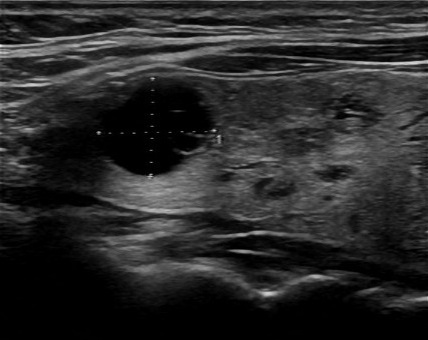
B-mode thyroid ultrasound.
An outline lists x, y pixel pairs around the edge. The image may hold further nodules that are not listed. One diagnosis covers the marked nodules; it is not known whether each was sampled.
{"nodules": [{"outline": [95, 114, 97, 152, 126, 173, 170, 173, 207, 151, 217, 216, 257, 228, 323, 231, 381, 206, 413, 180, 411, 140, 392, 109, 319, 76, 228, 80, 215, 108, 187, 79, 139, 74, 107, 93], "may_hold_touching_nodules": true}], "recorded_diagnosis": "benign"}